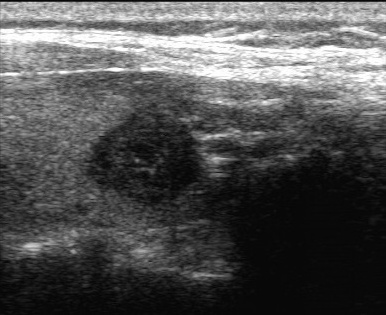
B-mode thyroid ultrasound.
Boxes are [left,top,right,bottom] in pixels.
Malignant nodule (needle biopsy): [81,99,206,213].